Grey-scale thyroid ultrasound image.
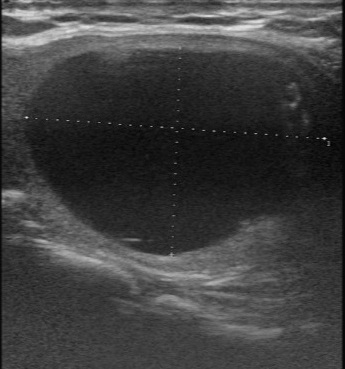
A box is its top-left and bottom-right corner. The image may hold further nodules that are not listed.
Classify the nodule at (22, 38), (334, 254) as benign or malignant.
Benign.